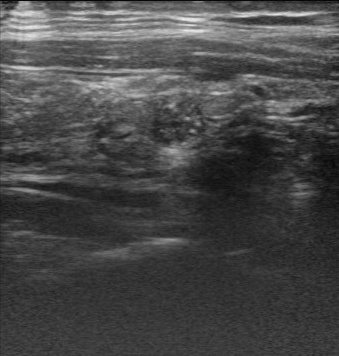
Still image from a thyroid ultrasound examination.
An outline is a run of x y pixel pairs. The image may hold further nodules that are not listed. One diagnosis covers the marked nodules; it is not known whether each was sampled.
Finding: There are two marked nodules (left to right): 93 120 92 144 100 157 136 158 144 142 146 127 131 117 115 112 107 113; 188 90 164 94 147 103 151 116 148 136 153 142 164 148 191 149 199 148 208 143 209 126 199 102.
Diagnosis on record: malignant, recorded for the image as a whole.